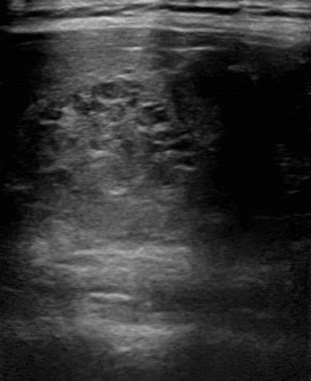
Thyroid sonogram, B-mode.
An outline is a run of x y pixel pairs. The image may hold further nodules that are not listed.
The nodule is at 39 115 30 143 38 170 59 190 83 201 125 205 165 196 192 180 203 165 202 144 173 115 152 84 143 79 114 77 85 83 51 100. Biopsy result: benign.